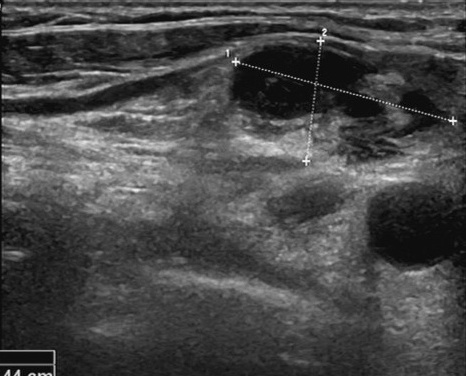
Still image from a thyroid ultrasound examination.
Calipers have been placed.
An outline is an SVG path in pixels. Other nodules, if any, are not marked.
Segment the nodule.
M232 65L230 113L235 123L259 144L303 162L340 167L388 163L427 150L454 125L444 106L408 72L361 47L322 38L287 39L258 45Z
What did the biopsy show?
Malignant.